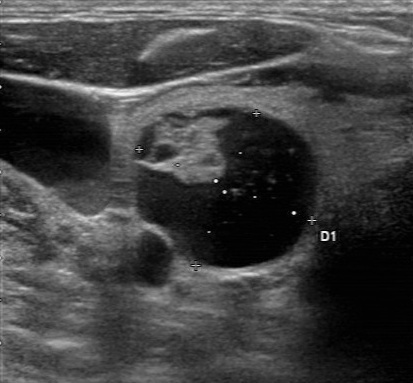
Thyroid sonogram, B-mode.
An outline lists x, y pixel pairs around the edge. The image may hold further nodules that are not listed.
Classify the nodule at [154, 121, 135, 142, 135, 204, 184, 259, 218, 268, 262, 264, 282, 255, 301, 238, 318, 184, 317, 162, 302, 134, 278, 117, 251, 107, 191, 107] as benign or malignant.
Benign.